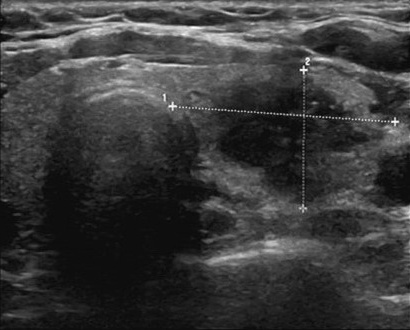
B-mode thyroid ultrasound.
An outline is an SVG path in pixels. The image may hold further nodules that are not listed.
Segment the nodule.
M210 86L216 103L209 123L218 138L220 158L252 170L269 196L300 208L309 207L331 181L330 165L323 156L367 151L383 143L387 130L345 107L335 93L321 88L306 67L277 62L266 76L251 73Z
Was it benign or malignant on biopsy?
Benign on needle biopsy.